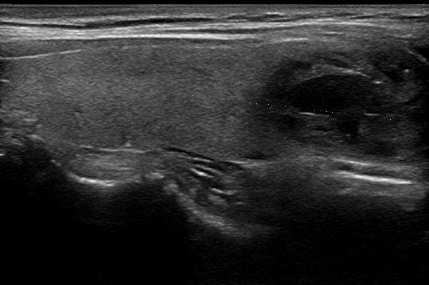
Neck ultrasound showing the thyroid, grey scale.
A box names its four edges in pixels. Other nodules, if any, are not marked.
Thyroid nodule: left=241, top=47, right=429, bottom=167. Cytology from needle biopsy was benign.